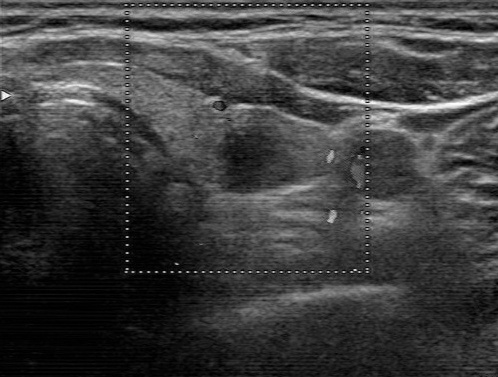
Ultrasound image of the thyroid gland.
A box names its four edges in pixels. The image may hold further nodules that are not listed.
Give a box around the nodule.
left=210, top=120, right=298, bottom=197
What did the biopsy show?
Benign.